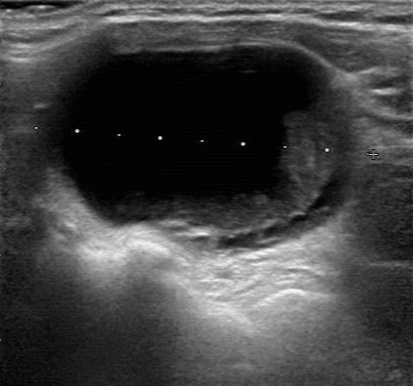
B-mode thyroid ultrasound.
Calipers have been placed.
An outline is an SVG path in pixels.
A nodule is marked at M345 101L317 61L283 46L124 53L91 60L48 102L38 132L57 186L96 222L256 247L316 226L333 212L352 161Z. Its width is about three quarters of the image's. It was benign on biopsy.